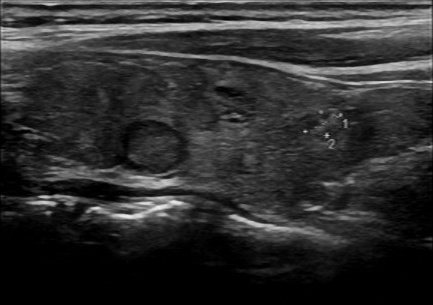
Neck ultrasound showing the thyroid, grey scale.
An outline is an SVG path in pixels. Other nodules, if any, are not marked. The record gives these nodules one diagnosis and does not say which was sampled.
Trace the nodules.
Two nodules are marked, from left to right: M115 146L116 158L129 170L141 173L161 174L170 172L185 165L193 157L187 136L167 122L157 119H136L123 124Z; M347 94L330 95L322 101L317 109L309 112H294L286 120L287 135L308 157L324 165L337 168L353 166L366 153L374 139V124L363 102Z.
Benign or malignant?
One diagnosis is recorded for this image: benign.